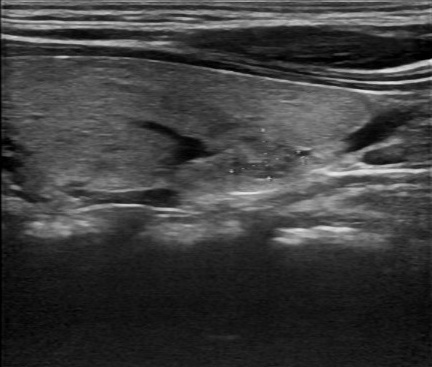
Grey-scale thyroid ultrasound image.
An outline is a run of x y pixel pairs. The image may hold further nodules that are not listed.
Nodule: 231 157 231 170 248 179 284 180 295 175 302 165 302 156 297 145 286 137 268 129 254 132 244 137 236 146
Biopsy result: benign